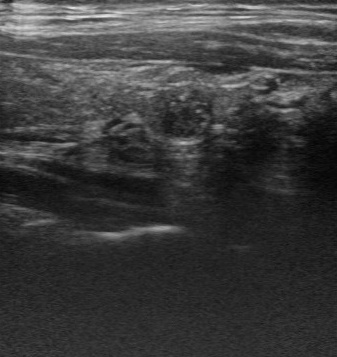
Thyroid sonogram, B-mode.
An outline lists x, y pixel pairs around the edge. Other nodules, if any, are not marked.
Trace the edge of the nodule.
[209, 91, 197, 84, 185, 82, 182, 85, 164, 87, 149, 95, 143, 106, 143, 123, 152, 135, 167, 143, 178, 144, 186, 141, 216, 119, 219, 107, 216, 99]
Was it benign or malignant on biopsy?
Malignant.